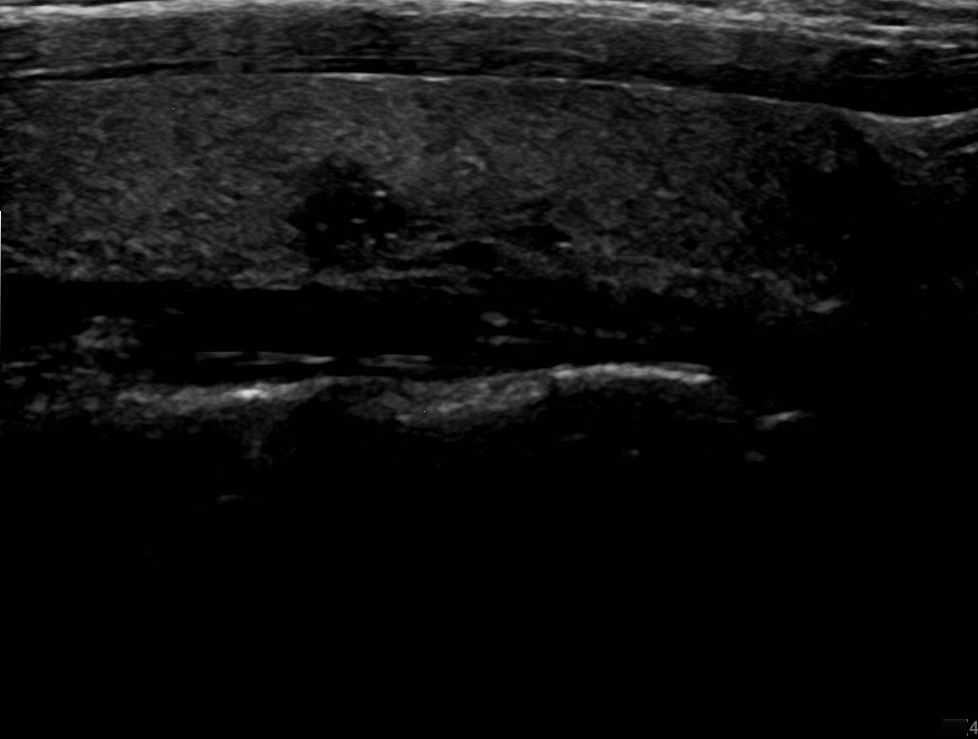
B-mode ultrasound of the thyroid.
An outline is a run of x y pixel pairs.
Finding: Thyroid nodule: 273 169 281 192 277 233 293 279 313 283 418 271 468 276 569 254 572 231 560 223 558 201 513 190 497 173 490 146 469 129 426 136 349 117 345 127 332 130 330 151. It spans about a third of the image width.
Biopsy outcome: malignant.